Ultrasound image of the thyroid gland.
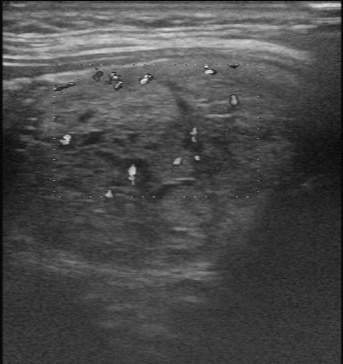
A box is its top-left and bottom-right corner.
Findings: The nodule is at (15, 76), (221, 266). Its width is about three fifths of the image's.
Cytology: benign.